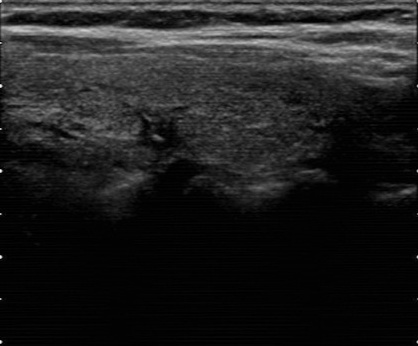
Still image from a thyroid ultrasound examination.
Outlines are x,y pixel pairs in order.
Biopsy-proven benign nodule at [143,113,137,127,145,143,153,148,164,151,179,150,187,145,191,137,193,123,188,114,181,110,165,106,151,108].